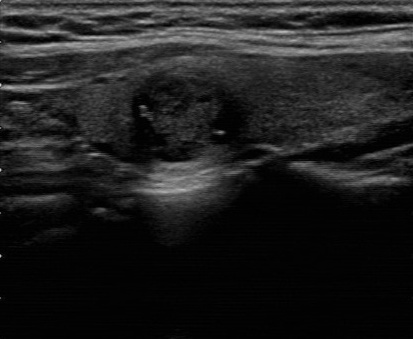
Thyroid sonogram, B-mode.
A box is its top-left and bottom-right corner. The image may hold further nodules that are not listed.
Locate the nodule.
(129, 66), (253, 167)
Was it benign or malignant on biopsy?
Cytology from needle biopsy was malignant.